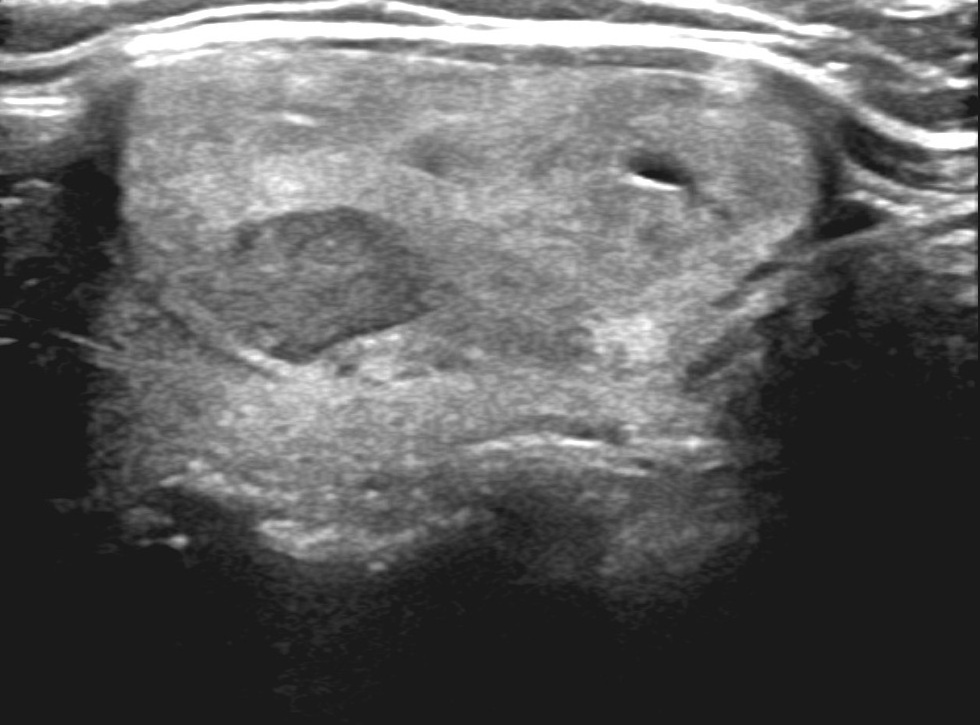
B-mode ultrasound of the thyroid.
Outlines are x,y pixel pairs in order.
Findings: The nodule is at [114,113,124,251,185,343,361,379,531,367,675,331,799,244,821,216,831,153,799,81,737,62,253,51,159,60].
Cytology: benign.